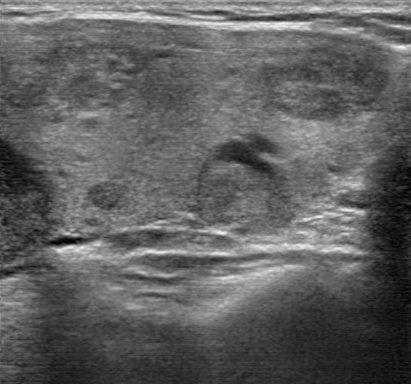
Still image from a thyroid ultrasound examination.
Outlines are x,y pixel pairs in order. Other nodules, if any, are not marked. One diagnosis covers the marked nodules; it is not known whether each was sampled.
Nodule 1: [137,60,130,51,118,47,93,45,61,50,49,61,45,72,45,86,52,99,84,111,110,107,130,96,139,71]
Nodule 2: [206,161,198,176,196,187,196,213,205,224,226,231,254,231,276,222,285,215,290,201,288,188,280,171,269,160,249,149,231,147]
Nodule 3: [262,68,265,82,278,104,306,119,329,120,365,111,380,100,390,79,388,69,359,63,336,51,277,51,264,59]
Recorded diagnosis: benign (for the image as a whole)